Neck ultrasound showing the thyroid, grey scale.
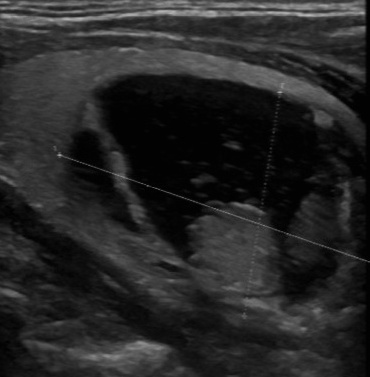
The image carries calipers.
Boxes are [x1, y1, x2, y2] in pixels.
Thyroid nodule: [59, 65, 365, 320]. It was benign on biopsy.